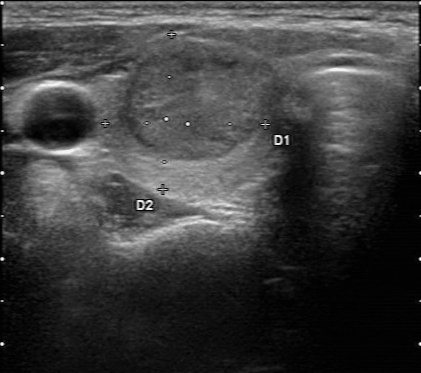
Neck ultrasound showing the thyroid, grey scale.
The image carries calipers.
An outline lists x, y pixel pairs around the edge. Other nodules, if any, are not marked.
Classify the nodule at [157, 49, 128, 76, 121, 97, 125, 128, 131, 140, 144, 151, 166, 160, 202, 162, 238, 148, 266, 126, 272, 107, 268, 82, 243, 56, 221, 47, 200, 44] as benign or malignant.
Cytology from needle biopsy was benign.